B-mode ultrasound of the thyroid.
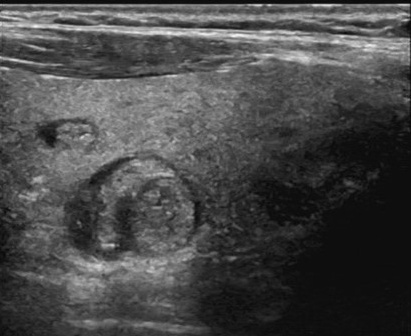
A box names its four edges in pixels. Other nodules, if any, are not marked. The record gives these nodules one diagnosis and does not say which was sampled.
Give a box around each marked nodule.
There are two marked nodules (left to right): left=35, top=114, right=101, bottom=161; left=62, top=149, right=212, bottom=265.
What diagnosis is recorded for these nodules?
The diagnosis recorded for this image is benign.